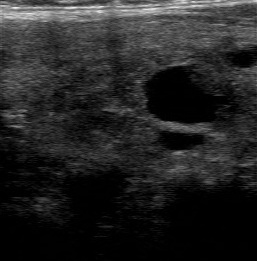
Thyroid sonogram, B-mode.
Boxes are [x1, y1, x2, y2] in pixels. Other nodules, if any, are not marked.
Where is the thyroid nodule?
[141, 52, 243, 153]
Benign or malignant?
Biopsy result: benign.